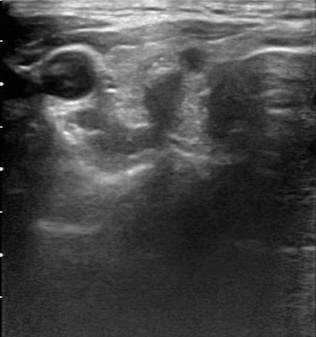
B-mode thyroid ultrasound.
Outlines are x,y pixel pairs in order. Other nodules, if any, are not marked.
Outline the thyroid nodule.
[210,50,203,45,191,45,155,51,148,55,139,64,135,73,133,84,140,92,151,97,173,96,182,90,190,77,207,72,210,65]
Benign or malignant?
Malignant.